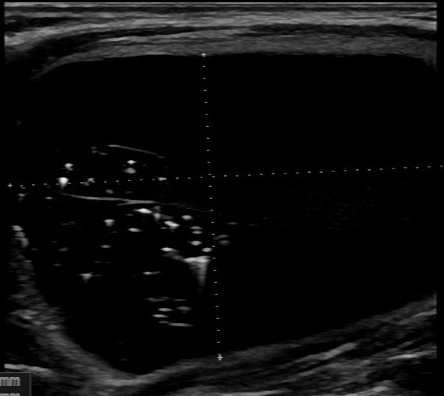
Still image from a thyroid ultrasound examination.
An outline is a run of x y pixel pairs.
Benign nodule (needle biopsy): 23 85 2 178 19 260 54 322 110 370 133 376 352 328 428 296 434 88 419 60 83 50.